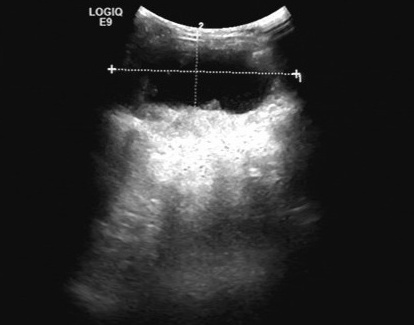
Grey-scale thyroid ultrasound image.
The image carries calipers.
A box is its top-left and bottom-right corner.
Finding: There is a thyroid nodule at (112, 39), (293, 124).
Biopsy outcome: benign.